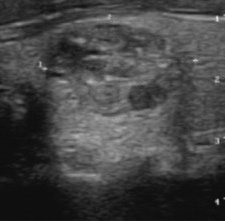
Neck ultrasound showing the thyroid, grey scale.
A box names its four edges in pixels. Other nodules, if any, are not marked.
Benign nodule (needle biopsy): left=40, top=17, right=198, bottom=118.